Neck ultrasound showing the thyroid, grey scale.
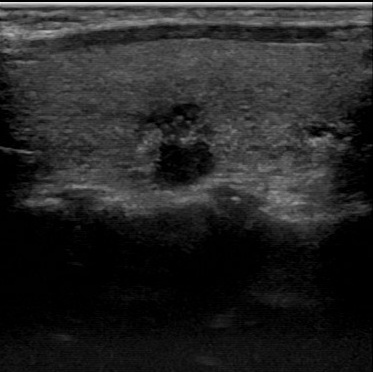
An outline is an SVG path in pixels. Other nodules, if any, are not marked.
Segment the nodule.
M144 101L136 111L128 165L129 181L139 193L167 204L206 202L209 191L222 185L233 166L242 135L237 124L205 103L177 94Z
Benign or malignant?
Malignant.